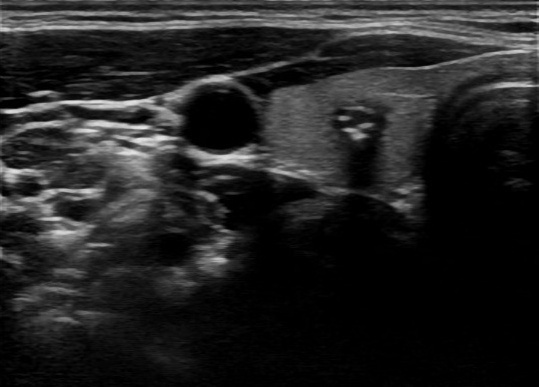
Still image from a thyroid ultrasound examination.
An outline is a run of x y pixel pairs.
Findings: Thyroid nodule: 337 103 333 110 330 125 346 140 361 144 377 141 385 133 388 126 393 123 391 111 371 100 364 98 348 98.
Cytology: malignant.